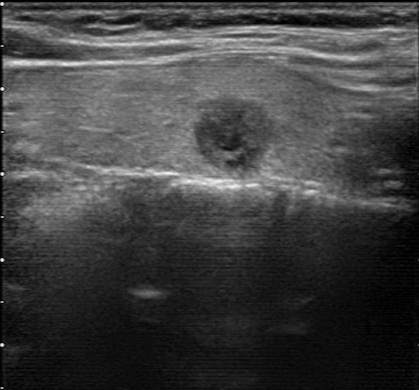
Still image from a thyroid ultrasound examination.
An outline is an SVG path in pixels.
A focal thyroid nodule is seen at M215 98L208 102L195 118V135L199 152L206 161L230 175L247 174L262 158L269 141L271 126L263 110L255 101L242 97Z. Needle biopsy: benign.